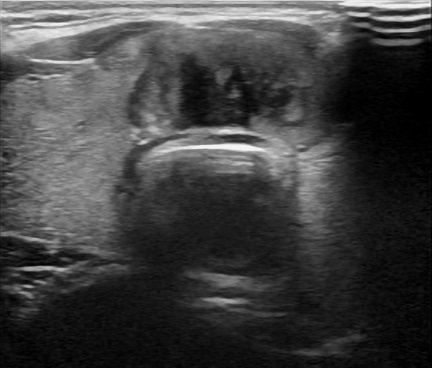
Neck ultrasound showing the thyroid, grey scale.
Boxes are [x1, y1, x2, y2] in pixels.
Location: [123, 25, 318, 148]
Cytology: malignant